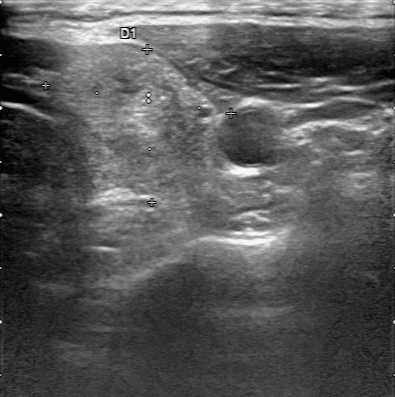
Thyroid sonogram, B-mode.
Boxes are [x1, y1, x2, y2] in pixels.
Finding: Thyroid nodule: [53, 41, 209, 207].
Biopsy outcome: malignant.